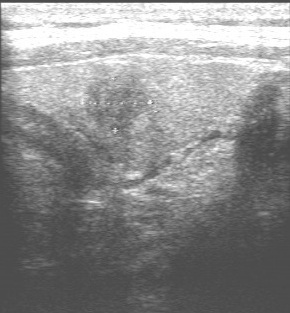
Grey-scale thyroid ultrasound image.
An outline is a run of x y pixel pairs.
Biopsy-proven malignant nodule at 135 75 127 73 103 73 91 78 84 84 81 93 82 116 93 125 96 135 103 142 129 131 132 125 141 116 153 110 154 103 144 81. Its width is about a quarter of the image's.